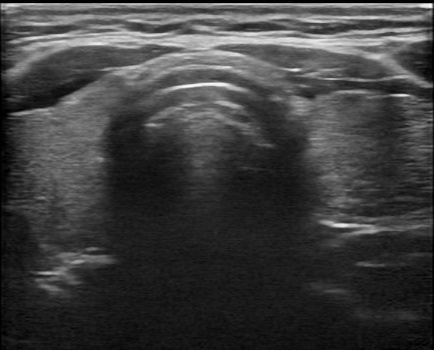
Neck ultrasound showing the thyroid, grey scale.
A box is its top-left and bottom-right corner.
A focal thyroid nodule is seen at (101, 63), (151, 87). It is recorded as malignant.